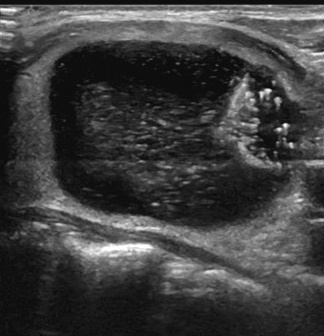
Grey-scale thyroid ultrasound image.
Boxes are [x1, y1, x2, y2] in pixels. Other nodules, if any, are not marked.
{"nodules": [{"box": [48, 40, 304, 231]}], "biopsy": "benign"}